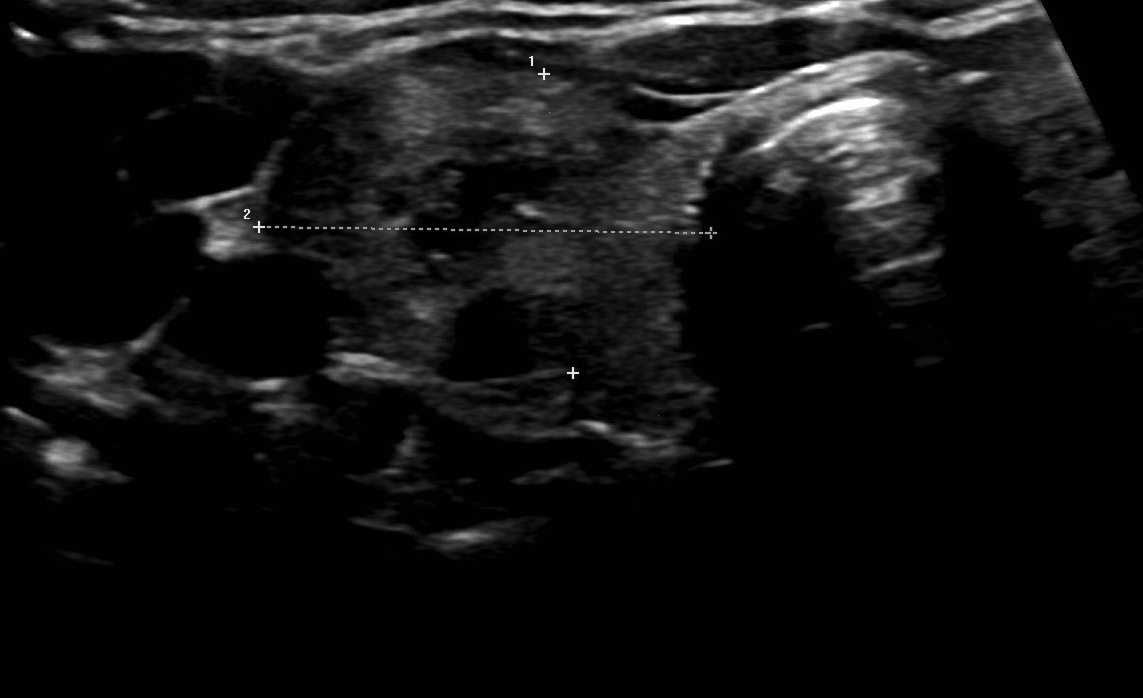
Grey-scale thyroid ultrasound image.
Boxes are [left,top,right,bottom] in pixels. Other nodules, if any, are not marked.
Nodule: [263,55,707,387]
Biopsy result: malignant